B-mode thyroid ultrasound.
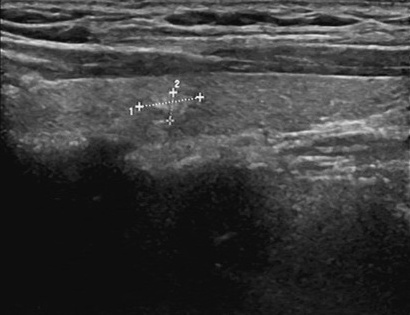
Calipers have been placed.
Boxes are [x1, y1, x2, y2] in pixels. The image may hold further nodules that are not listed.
Ultrasound: The nodule is at [136, 86, 197, 127]. It spans about a sixth of the image width.
Biopsy: benign.